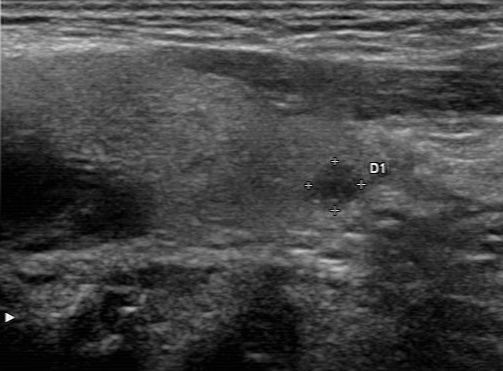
Still image from a thyroid ultrasound examination.
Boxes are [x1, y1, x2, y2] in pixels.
Ultrasound: There is a thyroid nodule at [307, 161, 362, 213].
Biopsy: malignant.